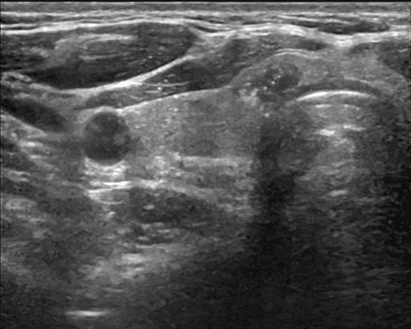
Grey-scale thyroid ultrasound image.
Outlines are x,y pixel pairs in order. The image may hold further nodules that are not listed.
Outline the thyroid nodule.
[296,63,272,61,263,66,250,67,238,73,230,84,232,97,240,106,260,115,267,122,298,94,303,75]
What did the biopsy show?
Needle biopsy: malignant.